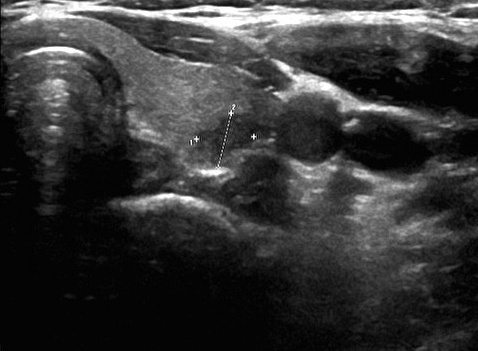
Grey-scale thyroid ultrasound image.
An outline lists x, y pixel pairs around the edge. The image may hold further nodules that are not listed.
{"nodules": [{"outline": [237, 113, 213, 113, 205, 117, 199, 124, 195, 136, 195, 148, 197, 155, 204, 166, 210, 168, 231, 167, 237, 164, 247, 155, 252, 146, 254, 135, 246, 120]}], "biopsy": "malignant"}